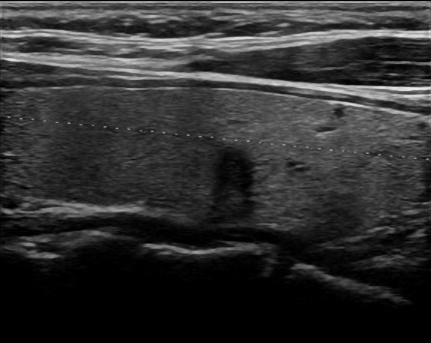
Neck ultrasound showing the thyroid, grey scale.
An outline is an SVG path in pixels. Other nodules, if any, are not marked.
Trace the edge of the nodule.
M221 143L212 155L209 163L211 175L215 184L229 188L248 187L254 180L256 173L255 162L251 154L241 146L230 143Z
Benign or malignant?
Biopsy result: malignant.